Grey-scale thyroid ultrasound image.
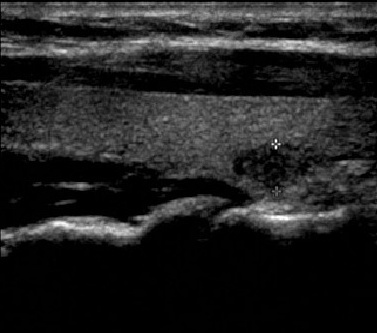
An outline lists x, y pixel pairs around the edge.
Biopsy-proven malignant nodule at [229, 150, 229, 166, 233, 174, 245, 182, 256, 199, 283, 204, 290, 189, 316, 178, 324, 163, 317, 148, 301, 141, 284, 141, 272, 136, 261, 143]. It spans about a quarter of the image width.